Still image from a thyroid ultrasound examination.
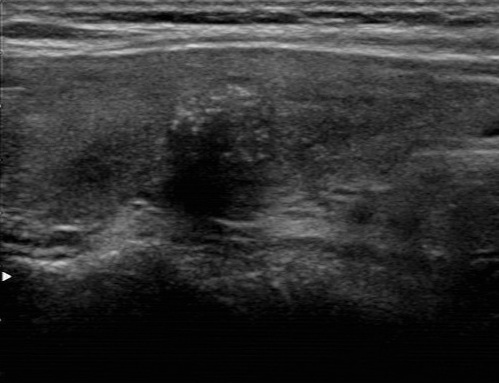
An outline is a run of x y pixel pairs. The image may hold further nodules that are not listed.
Location: 173 97 168 111 171 138 226 164 247 169 265 169 275 161 276 124 273 105 267 92 257 84 240 77 226 76 184 89
Cytology: malignant